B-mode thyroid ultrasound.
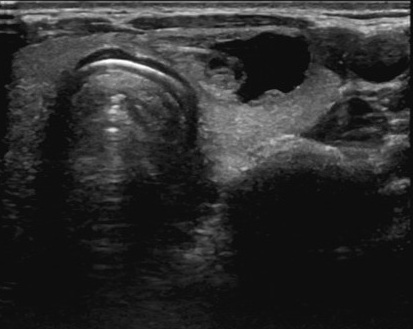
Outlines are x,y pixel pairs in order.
Findings: Thyroid nodule: [311,41,305,35,290,35,278,31,261,31,246,38,215,40,203,48,204,66,216,87,239,99,279,99,295,91,307,77,311,60].
Cytology: benign.